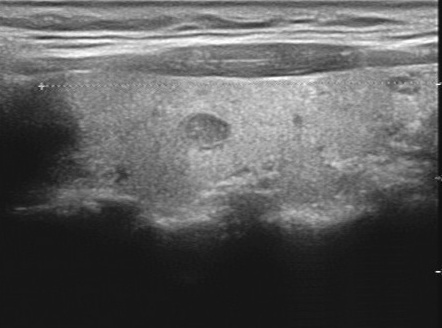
Thyroid sonogram, B-mode.
Calipers are visible.
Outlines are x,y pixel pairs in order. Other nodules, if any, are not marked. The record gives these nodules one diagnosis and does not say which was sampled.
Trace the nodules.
Two nodules are marked, from left to right: [185,116,180,131,181,133,200,147,224,148,231,131,217,113,199,112]; [382,80,392,89,412,96,424,90,411,74,396,75].
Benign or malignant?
The diagnosis recorded for this image is benign.